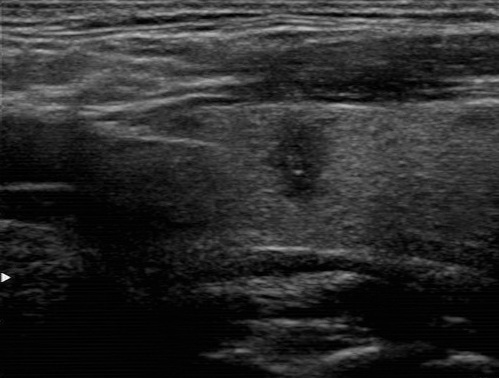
B-mode ultrasound of the thyroid.
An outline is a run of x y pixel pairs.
There is a thyroid nodule at 292 125 281 129 272 139 267 163 287 197 302 202 310 200 319 191 330 161 327 141 321 132 308 126. Cytology from needle biopsy was malignant.